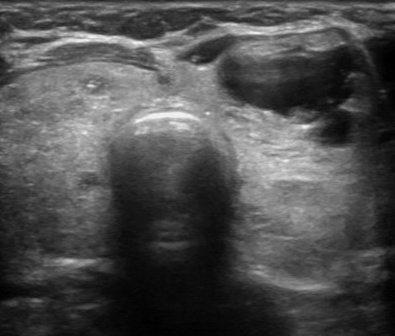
Thyroid sonogram, B-mode.
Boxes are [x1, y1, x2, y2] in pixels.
nodule: [218, 48, 374, 148]
biopsy: benign